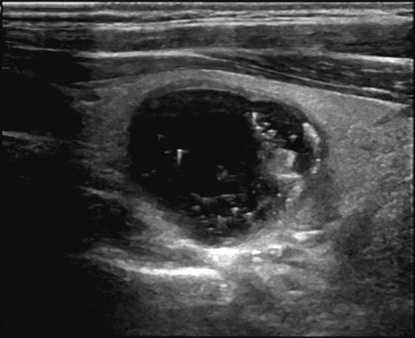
B-mode ultrasound of the thyroid.
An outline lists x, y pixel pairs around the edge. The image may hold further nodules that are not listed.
{"nodules": [{"outline": [139, 102, 121, 136, 125, 173, 134, 195, 190, 244, 237, 248, 284, 224, 326, 183, 331, 139, 322, 120, 307, 107, 244, 87, 193, 81, 168, 84]}], "biopsy": "benign"}